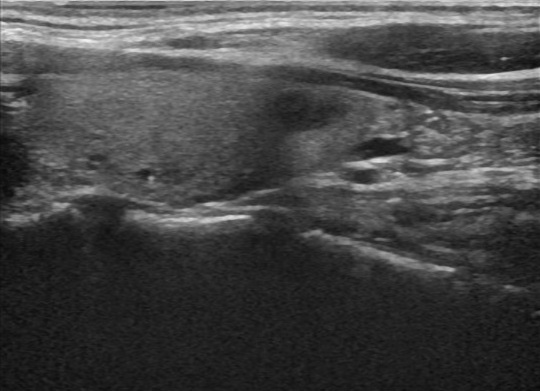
Still image from a thyroid ultrasound examination.
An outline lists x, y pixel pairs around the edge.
Ultrasound: The nodule is at [273, 95, 273, 106, 277, 117, 285, 126, 295, 131, 314, 132, 325, 129, 344, 118, 351, 106, 339, 99, 306, 90, 278, 90].
Biopsy: benign.